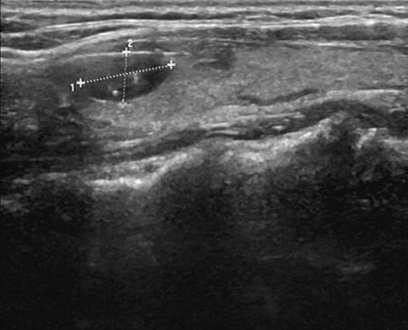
Grey-scale thyroid ultrasound image.
The image carries calipers.
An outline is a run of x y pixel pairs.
Finding: A nodule is marked at 173 61 167 59 163 49 160 48 145 53 136 53 128 50 91 61 83 67 78 82 86 96 95 103 104 105 124 103 156 93 171 74. Its width is about a quarter of the image's.
Biopsy outcome: benign.